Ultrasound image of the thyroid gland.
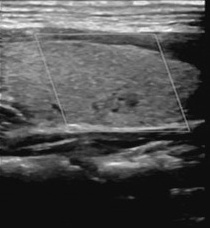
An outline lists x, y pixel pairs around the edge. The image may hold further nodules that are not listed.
{"nodules": [{"outline": [132, 94, 104, 95, 90, 103, 89, 114, 98, 117, 125, 114, 136, 104]}], "biopsy": "benign"}